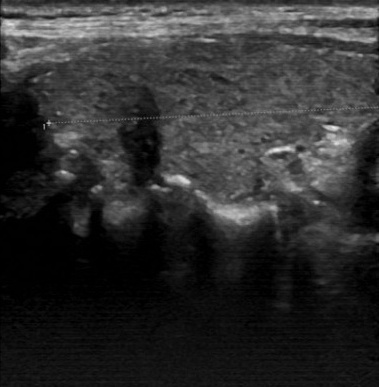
Neck ultrasound showing the thyroid, grey scale.
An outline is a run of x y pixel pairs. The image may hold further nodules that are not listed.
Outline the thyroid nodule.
141 84 133 97 117 109 112 129 116 160 125 169 132 188 146 190 158 174 163 147 160 102 154 89
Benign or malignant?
Malignant.